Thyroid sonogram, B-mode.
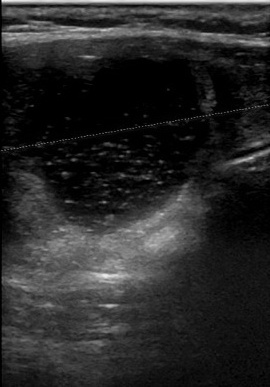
The image carries calipers.
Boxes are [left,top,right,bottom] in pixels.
Finding: A nodule is marked at [0,49,256,238].
Biopsy outcome: benign.